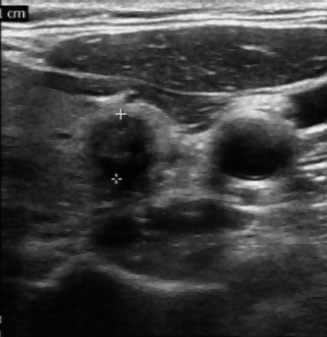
Still image from a thyroid ultrasound examination.
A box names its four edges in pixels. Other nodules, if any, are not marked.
Thyroid nodule: left=85, top=110, right=157, bottom=207. Biopsy result: benign.